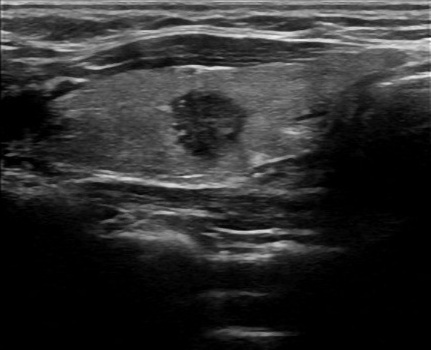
Still image from a thyroid ultrasound examination.
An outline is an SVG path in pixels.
Location: M170 99L167 103L169 108L167 124L174 142L188 156L218 161L224 160L237 150L247 112L239 102L211 85L183 92Z
Cytology: malignant